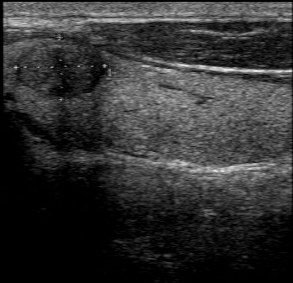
Neck ultrasound showing the thyroid, grey scale.
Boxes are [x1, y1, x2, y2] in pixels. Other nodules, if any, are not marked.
{"nodules": [{"box": [16, 36, 108, 94]}], "biopsy": "benign"}